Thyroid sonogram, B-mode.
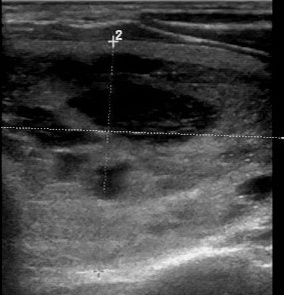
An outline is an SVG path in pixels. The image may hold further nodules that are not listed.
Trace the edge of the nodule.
M9 57L7 97L18 130L57 174L98 192L122 194L252 142L261 126V93L253 80L234 72L104 48L37 47Z
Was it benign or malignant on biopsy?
Benign.